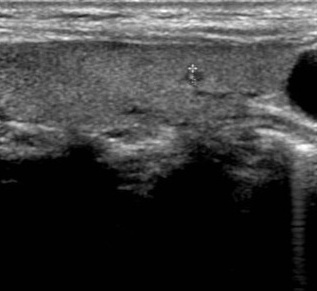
Thyroid sonogram, B-mode.
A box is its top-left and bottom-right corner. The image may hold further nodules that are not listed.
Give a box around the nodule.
(184, 67), (204, 90)
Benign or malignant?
The diagnosis on record is benign.